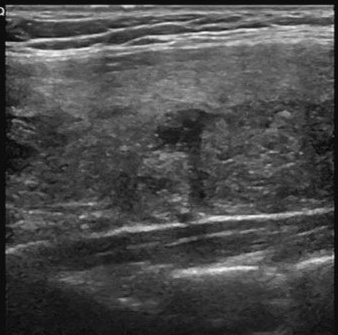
Neck ultrasound showing the thyroid, grey scale.
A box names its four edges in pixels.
Findings: A focal thyroid nodule is seen at left=152, top=93, right=334, bottom=223. It spans about half of the image width.
Cytology: benign.